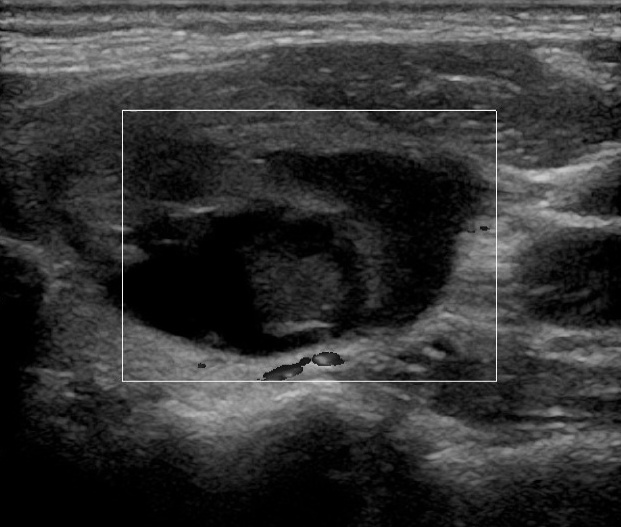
Still image from a thyroid ultrasound examination.
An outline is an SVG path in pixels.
Findings: Thyroid nodule: M29 168L35 199L109 304L163 337L257 358L417 320L452 279L454 237L478 225L493 193L481 163L452 150L233 145L162 127L139 129L109 154L40 157Z.
Cytology: benign.